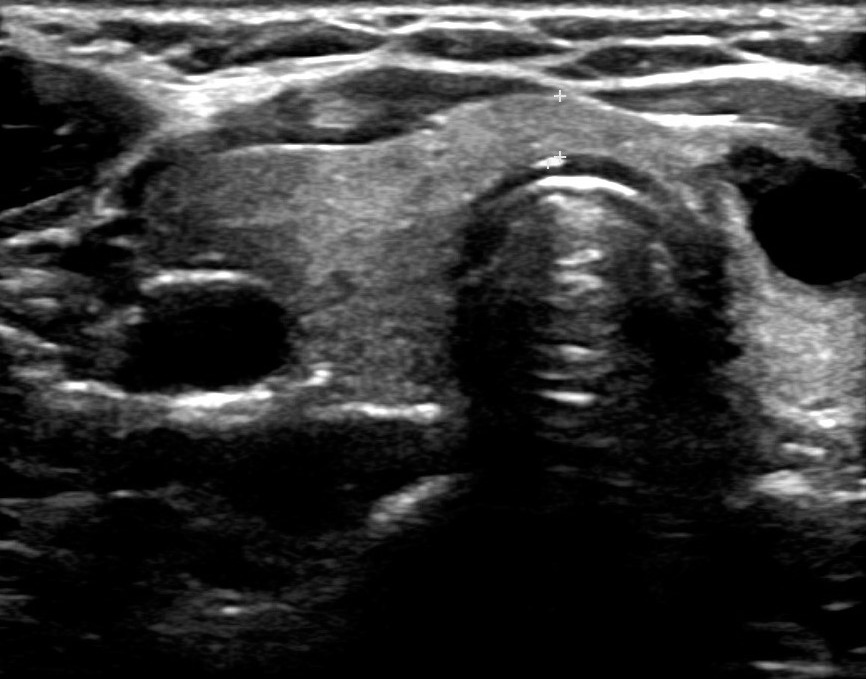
Neck ultrasound showing the thyroid, grey scale.
The image carries calipers.
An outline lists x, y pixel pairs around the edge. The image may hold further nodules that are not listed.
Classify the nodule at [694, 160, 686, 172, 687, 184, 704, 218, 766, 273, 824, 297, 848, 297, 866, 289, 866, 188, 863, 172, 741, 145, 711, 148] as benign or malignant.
Cytology from needle biopsy was benign.